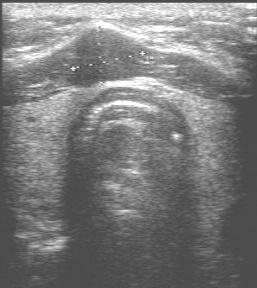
Still image from a thyroid ultrasound examination.
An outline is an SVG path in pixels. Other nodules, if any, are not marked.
nodule: M49 78L50 81L63 88L81 91L104 84L129 82L142 75L159 79L160 54L115 29L92 26L82 30L78 38L62 53L53 66Z
biopsy: malignant